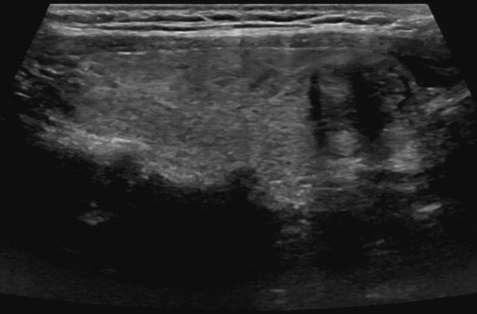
Neck ultrasound showing the thyroid, grey scale.
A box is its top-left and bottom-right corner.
Nodule: (306, 59), (420, 160)
Biopsy result: malignant